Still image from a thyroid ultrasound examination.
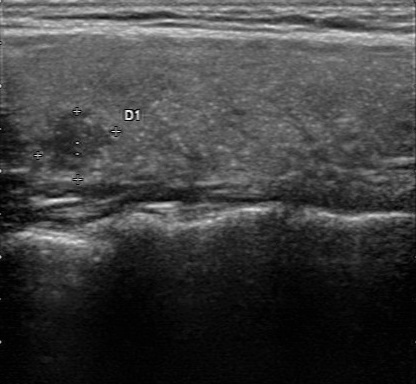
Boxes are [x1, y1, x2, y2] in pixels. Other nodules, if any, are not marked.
{"nodules": [{"box": [37, 107, 120, 176]}], "biopsy": "malignant"}